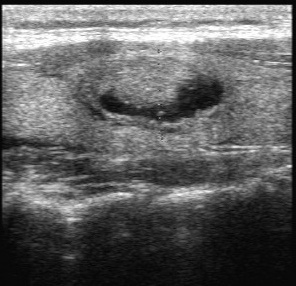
Thyroid sonogram, B-mode.
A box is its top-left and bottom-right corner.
Biopsy-proven benign nodule at (77, 55), (224, 129). It spans about half of the image width.